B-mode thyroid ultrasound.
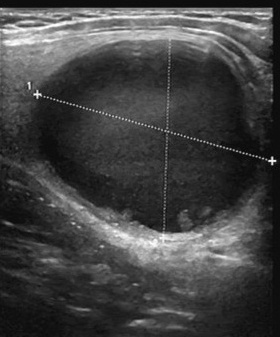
Calipers are visible.
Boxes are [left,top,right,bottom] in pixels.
Ultrasound: Thyroid nodule: [25,39,264,233].
Biopsy: benign.